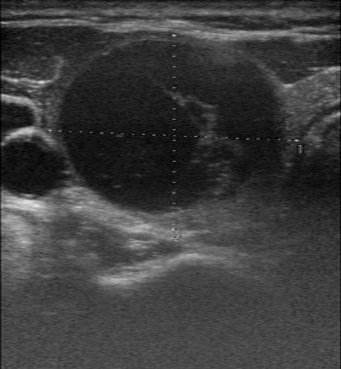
Thyroid sonogram, B-mode.
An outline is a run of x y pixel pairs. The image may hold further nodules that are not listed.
Finding: The nodule is at 70 74 57 100 56 133 80 183 103 198 169 219 235 219 262 207 286 186 296 148 291 106 272 72 250 51 207 35 140 32 103 47. Its width is about two thirds of the image's.
Biopsy outcome: benign.